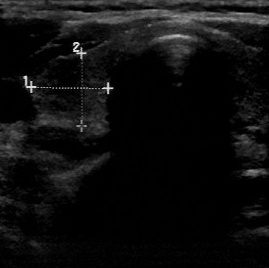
Grey-scale thyroid ultrasound image.
Calipers are visible.
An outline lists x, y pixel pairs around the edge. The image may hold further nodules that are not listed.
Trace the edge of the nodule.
[44, 60, 36, 68, 31, 82, 31, 91, 40, 111, 56, 122, 69, 125, 86, 125, 103, 109, 108, 93, 107, 85, 95, 62, 79, 49, 59, 53]
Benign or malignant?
It was benign on biopsy.